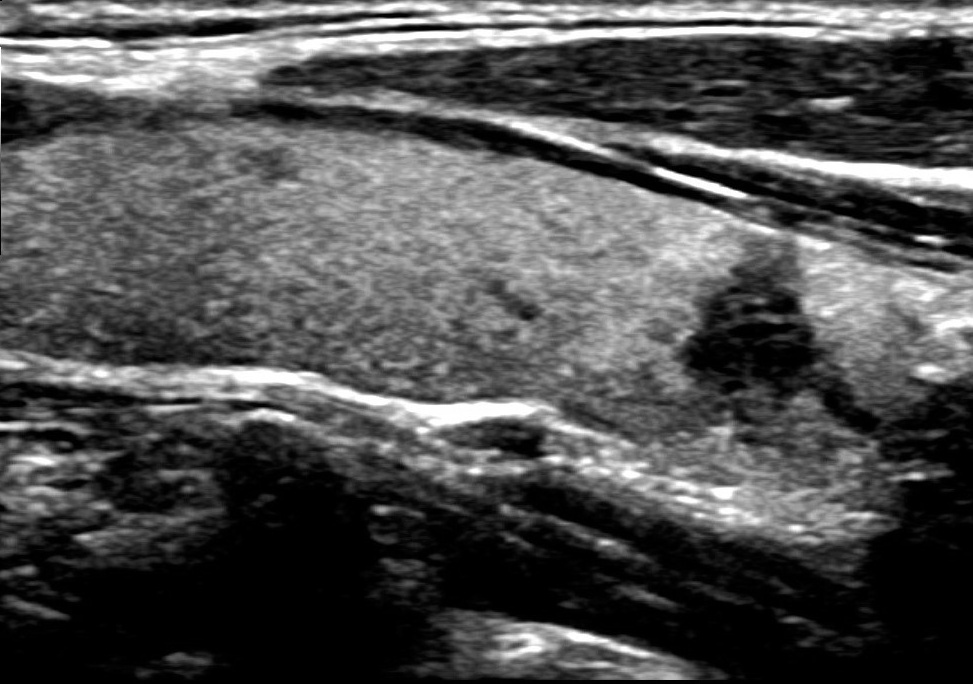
Thyroid sonogram, B-mode.
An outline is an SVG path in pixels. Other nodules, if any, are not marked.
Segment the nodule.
M730 261L724 271L698 282L693 306L701 322L677 345L673 361L700 394L721 404L743 425H768L811 390L823 353L791 283L773 270Z
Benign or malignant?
It was malignant on biopsy.